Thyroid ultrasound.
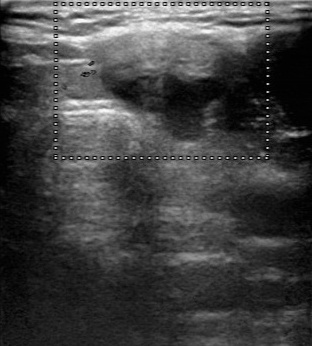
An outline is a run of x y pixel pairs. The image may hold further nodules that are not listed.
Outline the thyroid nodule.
104 51 99 82 122 106 168 137 223 151 253 153 286 126 282 104 251 61 223 43 181 31 150 28 120 37
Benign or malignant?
Biopsy result: benign.